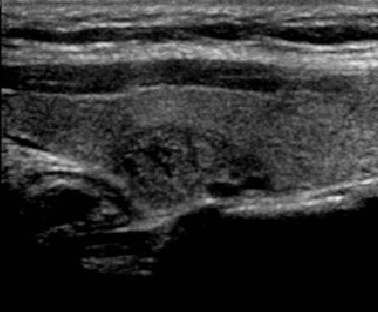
Still image from a thyroid ultrasound examination.
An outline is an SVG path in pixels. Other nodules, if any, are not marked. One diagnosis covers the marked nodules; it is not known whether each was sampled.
Ultrasound: A lobed area that may be several touching nodules is marked at M0 92V139L112 177L140 221L207 201L273 196L275 169L253 144L204 127L141 125L131 93Z.
Diagnosis: malignant, recorded for the image as a whole.